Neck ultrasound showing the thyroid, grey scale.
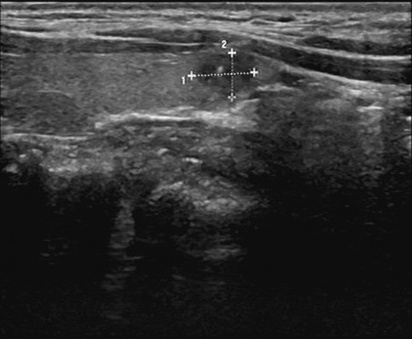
Calipers are visible.
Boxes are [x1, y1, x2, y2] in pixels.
Nodule: [189, 51, 257, 100]
Biopsy result: malignant